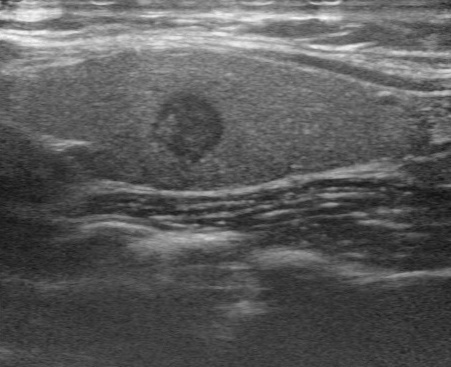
B-mode ultrasound of the thyroid.
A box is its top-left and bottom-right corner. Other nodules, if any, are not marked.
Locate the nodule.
(145, 88), (227, 170)
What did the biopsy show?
Biopsy result: malignant.